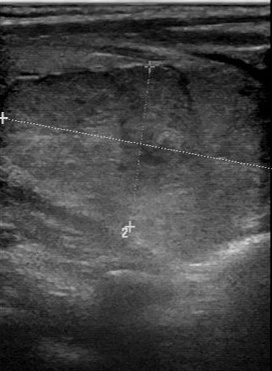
B-mode thyroid ultrasound.
Calipers have been placed.
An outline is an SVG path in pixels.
Benign nodule (needle biopsy): M6 95V172L19 193L99 234L189 246L231 243L249 234L263 212L265 109L249 77L139 62L38 70Z.